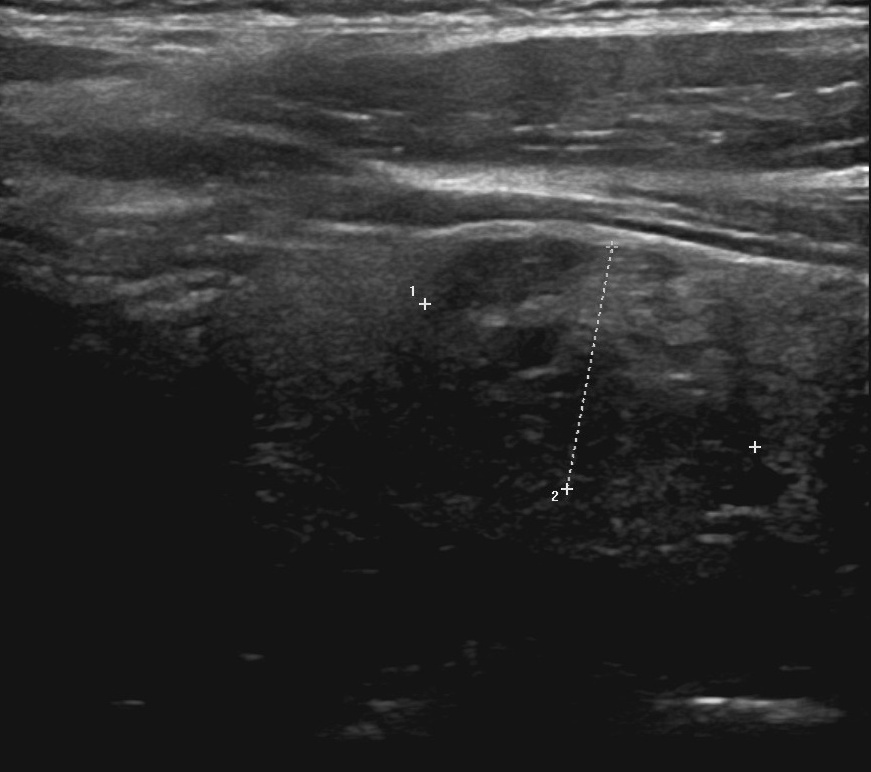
Grey-scale thyroid ultrasound image.
Calipers are visible.
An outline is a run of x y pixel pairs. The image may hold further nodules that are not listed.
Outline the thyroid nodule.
444 264 424 305 419 351 427 394 452 446 499 490 568 512 664 510 709 496 763 440 767 350 748 302 707 263 596 235 526 232
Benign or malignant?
Benign.